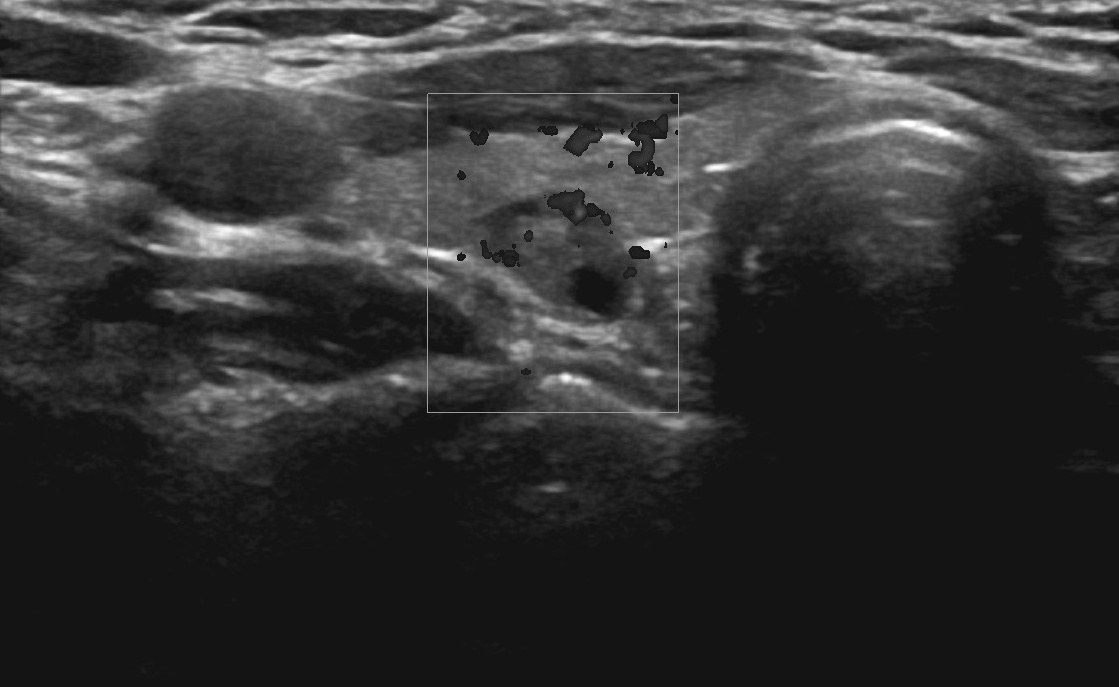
Thyroid ultrasound.
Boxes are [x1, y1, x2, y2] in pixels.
Ultrasound: Thyroid nodule: [483, 190, 645, 320]. It spans about an eighth of the image width.
Biopsy: benign.